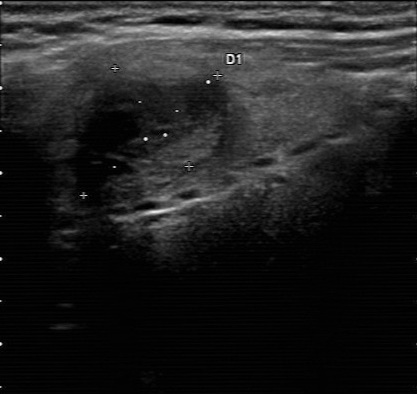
Neck ultrasound showing the thyroid, grey scale.
The image carries calipers.
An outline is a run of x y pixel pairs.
Thyroid nodule: 214 68 183 57 159 55 126 61 99 76 86 89 75 116 74 161 83 195 95 205 138 204 185 183 210 166 229 135 230 124 229 98. Benign on needle biopsy.